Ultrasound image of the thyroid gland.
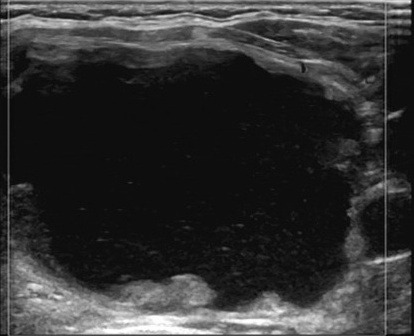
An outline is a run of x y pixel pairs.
The nodule is at 24 47 13 87 15 214 33 254 94 305 201 319 306 314 339 302 374 259 375 124 327 61 224 34 82 33. Benign on needle biopsy.